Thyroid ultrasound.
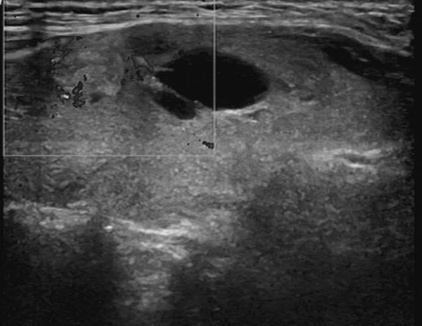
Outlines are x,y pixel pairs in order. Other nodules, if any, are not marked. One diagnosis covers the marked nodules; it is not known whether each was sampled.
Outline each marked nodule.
There are two marked nodules (left to right): [55,49,49,73,59,96,66,99,99,99,111,97,121,89,127,72,127,54,120,43,98,39,74,39,62,42]; [152,82,157,99,175,119,202,118,224,112,248,110,262,103,269,91,267,72,242,59,217,55,205,49,187,50,158,70].
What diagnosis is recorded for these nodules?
The diagnosis recorded for this image is benign.